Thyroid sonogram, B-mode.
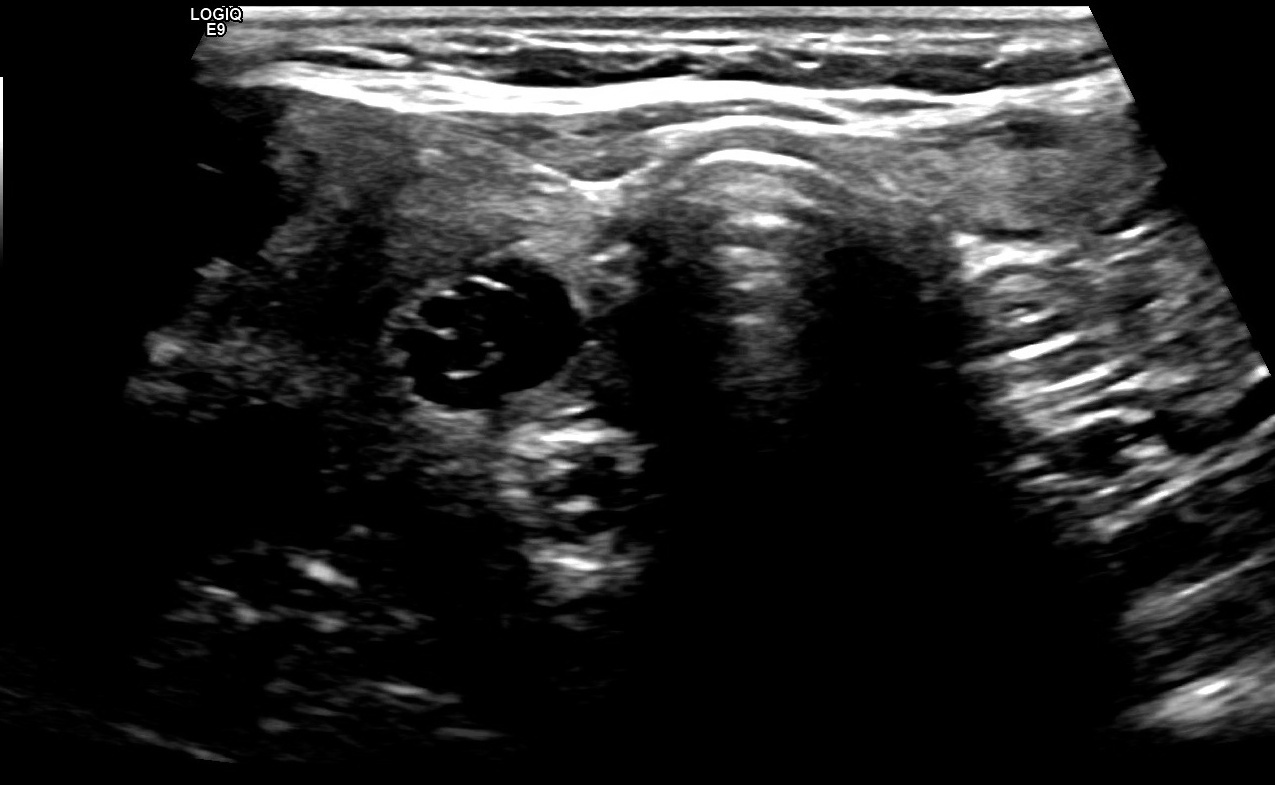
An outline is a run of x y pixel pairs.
Nodule: 569 283 557 269 533 257 495 252 472 259 442 288 414 306 390 347 412 400 442 412 479 412 546 388 574 362 585 344
Biopsy result: malignant